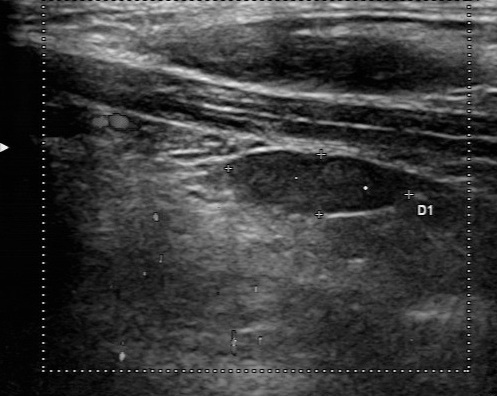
Ultrasound image of the thyroid gland.
Calipers are visible.
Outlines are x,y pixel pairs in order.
Benign nodule (needle biopsy): [226,173,247,190,281,207,315,216,351,216,391,210,410,194,404,176,392,168,338,156,324,158,296,150,263,148,249,151,228,161]. Its width is about a third of the image's.